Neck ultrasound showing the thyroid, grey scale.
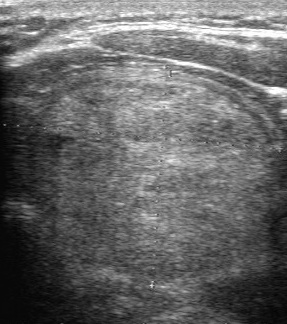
Calipers have been placed.
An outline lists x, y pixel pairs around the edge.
Biopsy-proven benign nodule at [39, 83, 25, 120, 24, 175, 31, 212, 52, 252, 143, 289, 225, 285, 270, 268, 287, 175, 283, 117, 270, 92, 224, 72, 136, 58, 67, 62].